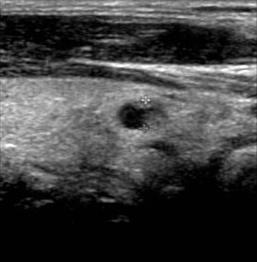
B-mode ultrasound of the thyroid.
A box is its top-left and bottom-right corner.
Biopsy-proven benign nodule at (116, 97), (169, 134).